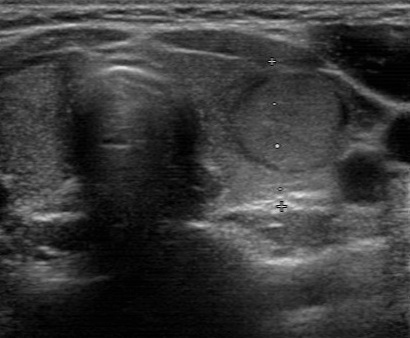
Grey-scale thyroid ultrasound image.
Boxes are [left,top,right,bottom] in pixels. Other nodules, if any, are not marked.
Nodule: [229,74,346,171]
Biopsy result: benign